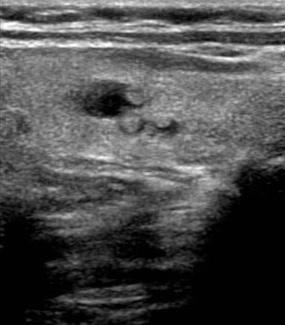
Neck ultrasound showing the thyroid, grey scale.
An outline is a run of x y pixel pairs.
A nodule is marked at 61 90 61 98 66 109 100 128 149 140 165 140 179 134 180 108 171 91 159 83 107 76 76 76 67 79. Needle biopsy: benign.